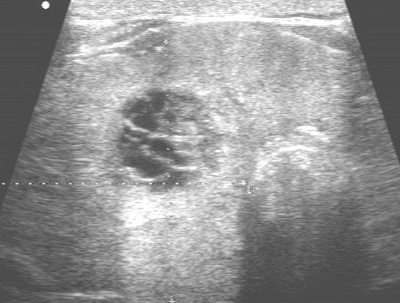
Grey-scale thyroid ultrasound image.
Calipers have been placed.
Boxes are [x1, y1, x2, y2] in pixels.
Ultrasound: A nodule is marked at [110, 89, 222, 194].
Biopsy: benign.